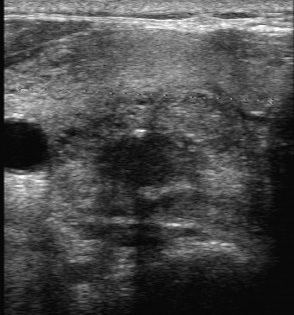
Grey-scale thyroid ultrasound image.
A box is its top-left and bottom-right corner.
The nodule is at (52, 91), (264, 232). Cytology from needle biopsy was benign.